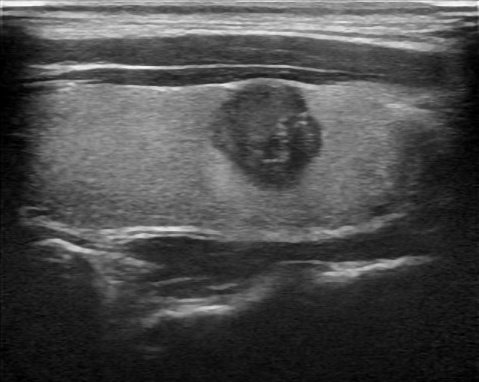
B-mode thyroid ultrasound.
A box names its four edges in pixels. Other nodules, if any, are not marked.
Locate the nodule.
left=210, top=78, right=323, bottom=193
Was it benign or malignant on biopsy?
Malignant on needle biopsy.